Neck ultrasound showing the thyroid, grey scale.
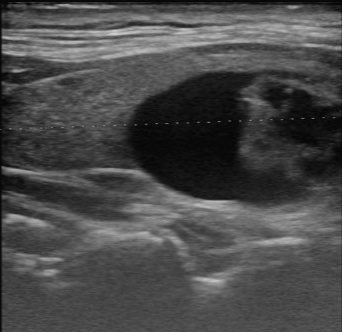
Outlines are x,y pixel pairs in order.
Findings: Thyroid nodule: [131,112,125,137,132,159,149,178,178,193,215,202,295,207,333,194,341,182,339,103,332,85,311,74,247,70,191,75,149,94]. It spans about three fifths of the image width.
Cytology: benign.